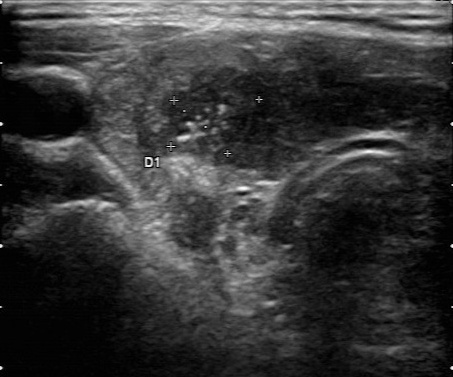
Thyroid sonogram, B-mode.
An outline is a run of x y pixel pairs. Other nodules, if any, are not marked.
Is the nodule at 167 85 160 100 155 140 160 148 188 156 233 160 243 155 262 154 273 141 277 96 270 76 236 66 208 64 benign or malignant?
Biopsy result: malignant.